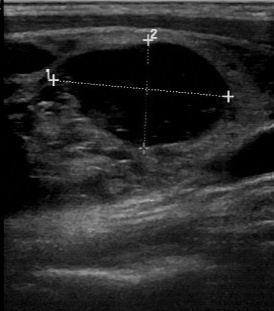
Neck ultrasound showing the thyroid, grey scale.
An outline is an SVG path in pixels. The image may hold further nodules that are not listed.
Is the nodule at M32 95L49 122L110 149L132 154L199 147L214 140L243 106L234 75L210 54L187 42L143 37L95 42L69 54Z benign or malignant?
Needle biopsy: benign.